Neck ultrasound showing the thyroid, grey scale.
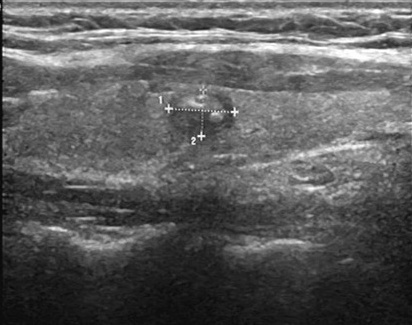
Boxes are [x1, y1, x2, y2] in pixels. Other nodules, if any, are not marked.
{"nodules": [{"box": [166, 87, 232, 139]}], "biopsy": "benign"}